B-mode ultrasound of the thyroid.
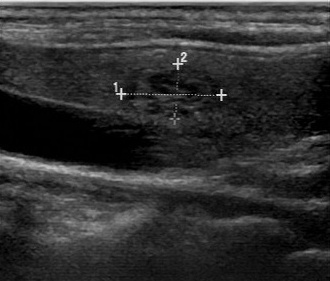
Calipers are visible.
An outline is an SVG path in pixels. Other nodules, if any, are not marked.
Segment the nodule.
M117 92L119 101L127 110L135 114L165 121L196 117L216 106L220 98V94L212 80L201 71L193 67L173 64H158L140 68L130 73Z
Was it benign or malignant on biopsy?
Benign.